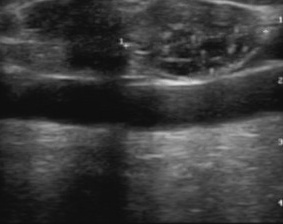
Still image from a thyroid ultrasound examination.
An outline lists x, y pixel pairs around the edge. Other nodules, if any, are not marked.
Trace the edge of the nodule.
[114, 28, 115, 38, 140, 69, 163, 81, 197, 83, 219, 79, 253, 58, 271, 36, 274, 19, 263, 10, 224, 1, 157, 0, 149, 2]
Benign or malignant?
Needle biopsy: malignant.